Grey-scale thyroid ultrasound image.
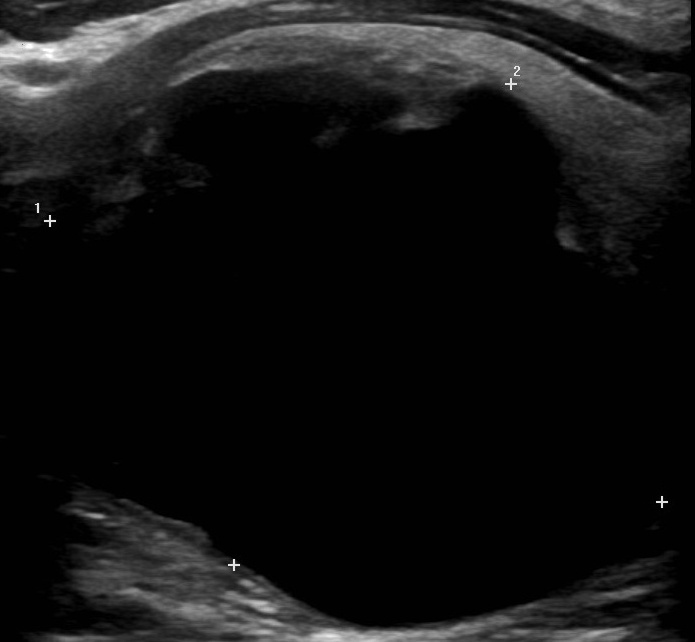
Calipers have been placed.
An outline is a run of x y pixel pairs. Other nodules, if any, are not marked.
Finding: A focal thyroid nodule is seen at 41 198 19 253 36 388 87 483 147 531 327 613 449 624 591 574 653 524 667 405 652 241 601 153 528 94 411 57 262 62 118 120.
Biopsy outcome: benign.